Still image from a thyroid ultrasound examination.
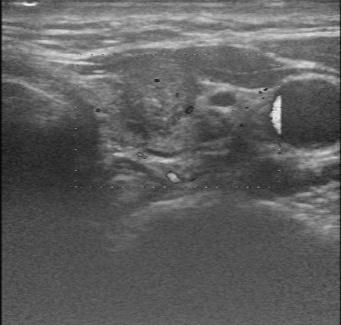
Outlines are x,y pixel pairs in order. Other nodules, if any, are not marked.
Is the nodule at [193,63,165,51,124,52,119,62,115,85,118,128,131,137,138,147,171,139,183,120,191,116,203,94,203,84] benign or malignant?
Needle biopsy: malignant.